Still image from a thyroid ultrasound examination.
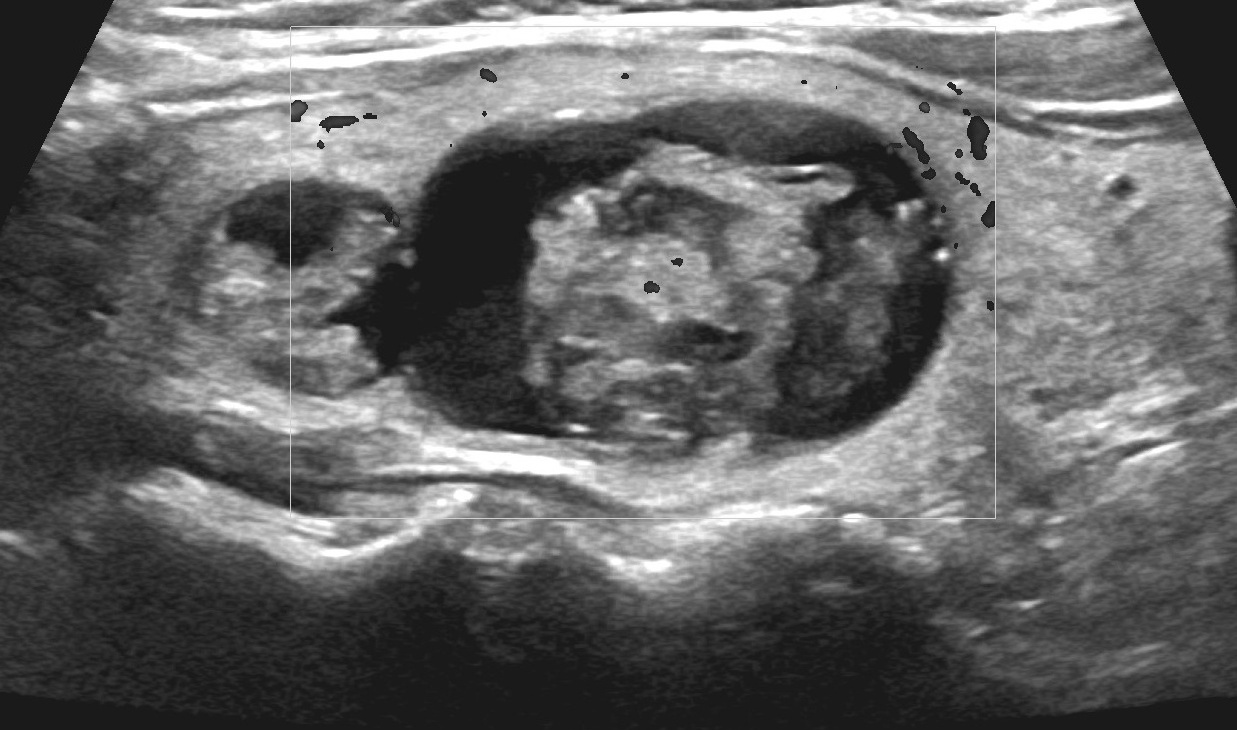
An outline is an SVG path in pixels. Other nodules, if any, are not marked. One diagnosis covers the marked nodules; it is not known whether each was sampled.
Nodule: M963 223L919 144L881 117L809 95L688 92L502 114L397 209L326 177L250 187L195 229L178 286L201 332L290 394L396 384L468 444L770 461L906 406L961 311Z (lobed; may hold touching nodules)
Recorded diagnosis: malignant (for the image as a whole)